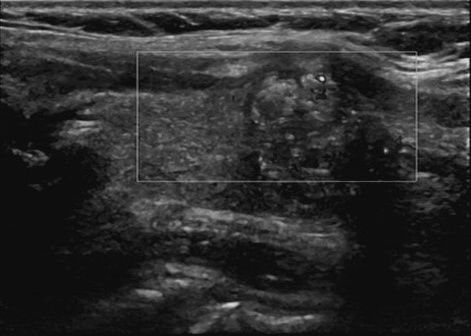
Thyroid ultrasound.
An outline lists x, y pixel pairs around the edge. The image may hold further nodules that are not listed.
{"nodules": [{"outline": [270, 67, 257, 76, 245, 94, 242, 146, 256, 176, 288, 191, 321, 187, 337, 173, 358, 132, 360, 111, 355, 95, 343, 79, 331, 74, 292, 67]}], "biopsy": "malignant"}